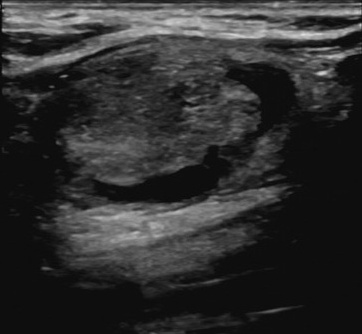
Grey-scale thyroid ultrasound image.
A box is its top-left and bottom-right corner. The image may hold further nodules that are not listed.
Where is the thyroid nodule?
(29, 35), (299, 204)
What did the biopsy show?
Needle biopsy: benign.